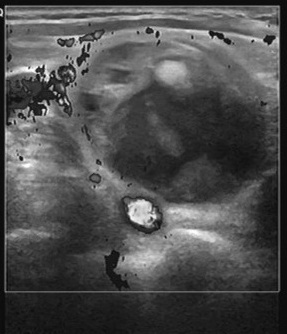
Thyroid ultrasound.
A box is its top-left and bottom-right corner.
nodule: (80, 34), (264, 212)
biopsy: benign